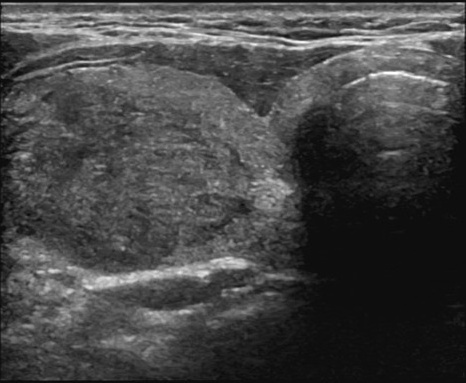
B-mode ultrasound of the thyroid.
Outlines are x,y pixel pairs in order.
Nodule: [0,103,0,222,6,232,83,269,142,273,240,253,279,226,297,195,248,137,128,85,56,74,15,87]
Biopsy result: malignant